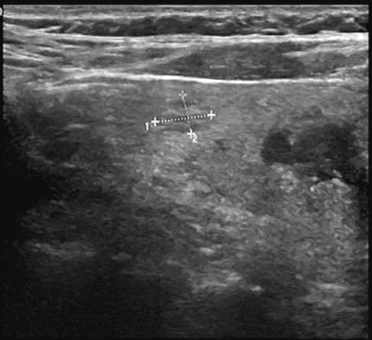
B-mode thyroid ultrasound.
The image carries calipers.
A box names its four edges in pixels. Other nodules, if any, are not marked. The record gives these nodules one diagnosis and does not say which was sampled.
There are two marked nodules (left to right): left=153, top=94, right=211, bottom=132; left=261, top=114, right=366, bottom=185. One diagnosis is recorded for this image: benign.